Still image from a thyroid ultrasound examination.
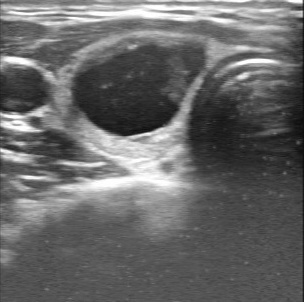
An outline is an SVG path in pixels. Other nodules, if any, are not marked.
Thyroid nodule: M207 39L132 35L91 47L79 57L73 72L75 109L98 130L117 138H139L167 128L178 116L194 82L206 66L209 56Z. It was benign on biopsy.